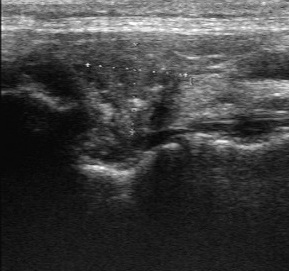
Neck ultrasound showing the thyroid, grey scale.
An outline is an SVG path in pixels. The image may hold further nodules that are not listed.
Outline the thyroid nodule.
M67 49L64 60L79 105L94 129L114 138L135 140L176 123L183 110L184 86L190 72L185 54L160 45L120 39H86L80 43L74 42Z
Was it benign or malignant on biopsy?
Malignant.